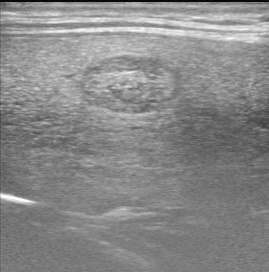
B-mode thyroid ultrasound.
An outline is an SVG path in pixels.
Nodule: M82 85L86 98L120 112H145L159 107L174 98L178 85L175 67L166 60L156 57L112 58L99 62L85 69Z
Biopsy result: benign